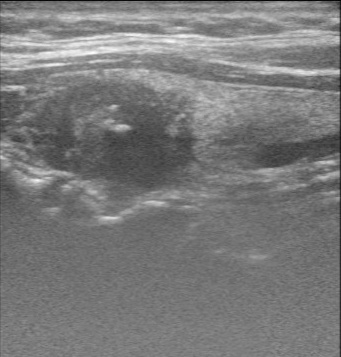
Still image from a thyroid ultrasound examination.
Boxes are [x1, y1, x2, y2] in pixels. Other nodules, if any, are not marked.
{"nodules": [{"box": [31, 79, 202, 194]}], "biopsy": "malignant"}